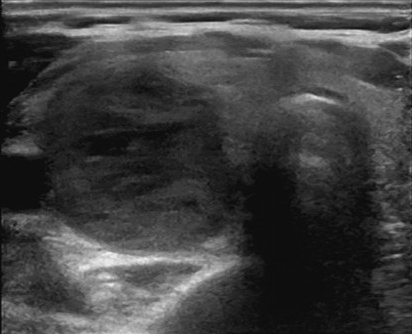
Thyroid sonogram, B-mode.
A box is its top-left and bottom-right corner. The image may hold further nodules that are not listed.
Thyroid nodule: (42, 70), (233, 254). Benign on needle biopsy.